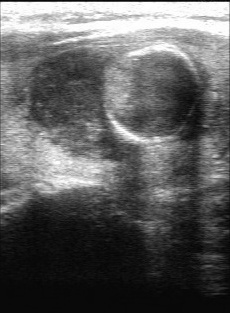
B-mode thyroid ultrasound.
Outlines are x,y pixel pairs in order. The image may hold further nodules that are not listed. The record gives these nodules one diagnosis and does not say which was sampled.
One lobed outline is marked, which may hold touching nodules: [212,73,196,47,173,37,147,36,116,49,103,60,101,47,56,52,20,74,8,96,11,107,30,118,47,145,78,161,118,164,124,146,113,124,135,142,149,146,182,143,197,133]. One diagnosis is recorded for this image: malignant.